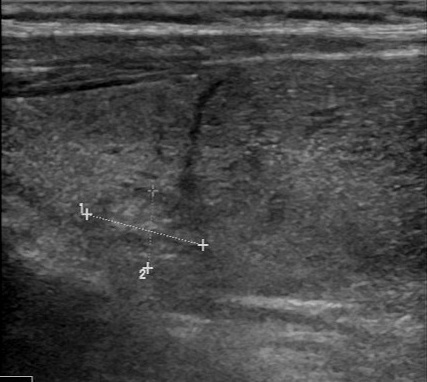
B-mode thyroid ultrasound.
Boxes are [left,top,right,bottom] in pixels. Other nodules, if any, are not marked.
A focal thyroid nodule is seen at [88,182,204,268]. It was benign on biopsy.